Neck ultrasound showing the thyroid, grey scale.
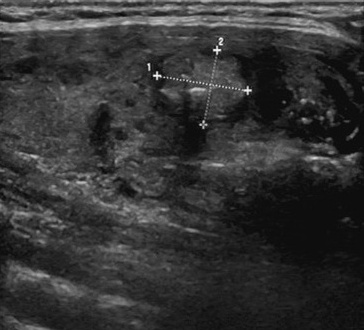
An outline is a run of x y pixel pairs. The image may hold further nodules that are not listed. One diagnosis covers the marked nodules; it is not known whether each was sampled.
Finding: A lobed area that may be several touching nodules is marked at 148 68 148 88 160 116 176 123 216 122 248 109 276 130 340 148 354 145 363 133 362 109 342 64 323 50 279 42 242 55 212 52 181 40 157 52.
Diagnosis on record: malignant, recorded for the image as a whole.